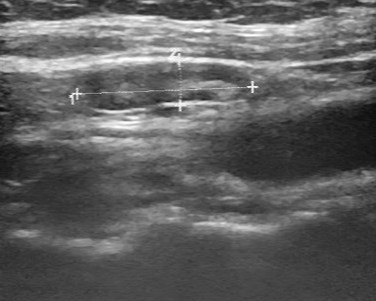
Grey-scale thyroid ultrasound image.
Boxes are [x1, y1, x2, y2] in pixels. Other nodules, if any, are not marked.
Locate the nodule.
[68, 61, 251, 120]
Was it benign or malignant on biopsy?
Benign.